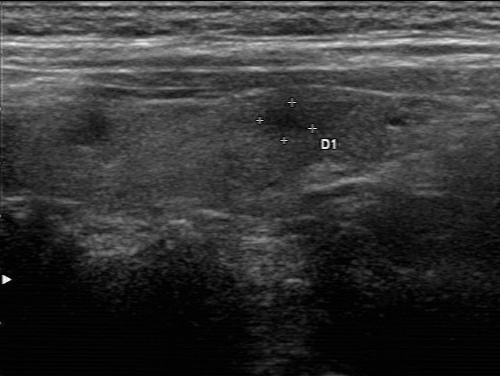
Neck ultrasound showing the thyroid, grey scale.
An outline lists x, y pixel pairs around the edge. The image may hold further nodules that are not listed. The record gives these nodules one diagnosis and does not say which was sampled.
Findings: There are two marked nodules (left to right): [104, 121, 93, 115, 77, 118, 69, 123, 66, 129, 65, 137, 70, 141, 79, 144, 96, 143, 104, 136]; [258, 117, 258, 125, 261, 133, 270, 139, 287, 144, 305, 139, 311, 134, 315, 127, 315, 117, 311, 105, 309, 102, 302, 99, 276, 99, 268, 103].
Recorded diagnosis: benign, recorded for the image as a whole.